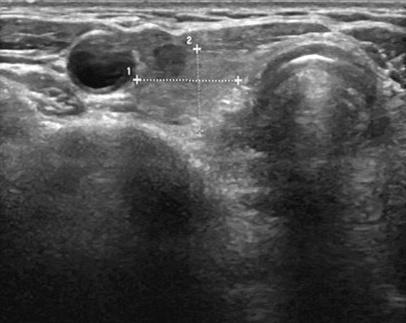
Neck ultrasound showing the thyroid, grey scale.
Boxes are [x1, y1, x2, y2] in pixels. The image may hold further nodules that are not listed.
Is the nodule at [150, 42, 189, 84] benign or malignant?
The diagnosis on record is malignant.